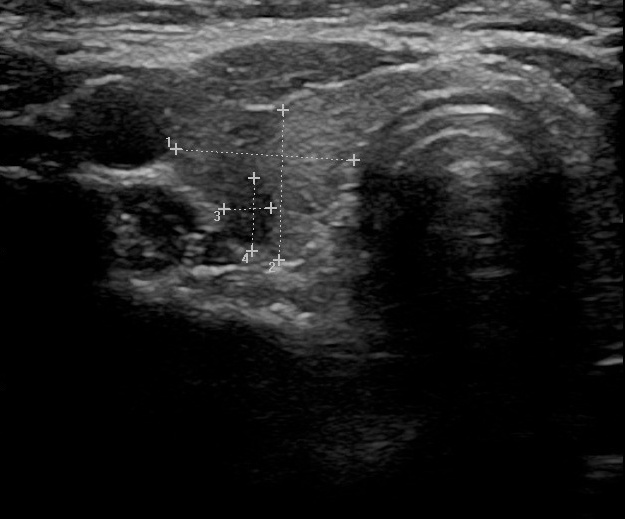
B-mode thyroid ultrasound.
The image carries calipers.
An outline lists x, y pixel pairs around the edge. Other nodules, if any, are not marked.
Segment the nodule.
[261, 173, 248, 174, 231, 184, 223, 202, 223, 222, 227, 232, 239, 247, 255, 255, 264, 253, 275, 247, 279, 239, 280, 210, 271, 181]
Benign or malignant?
Cytology from needle biopsy was benign.